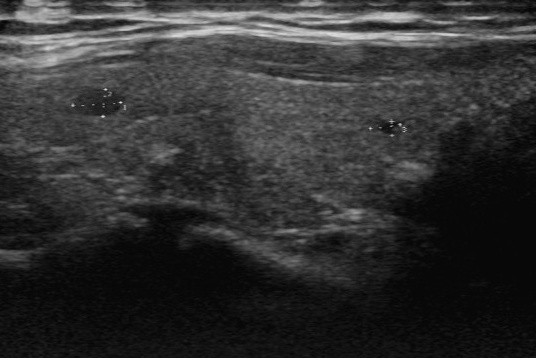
Thyroid sonogram, B-mode.
Calipers have been placed.
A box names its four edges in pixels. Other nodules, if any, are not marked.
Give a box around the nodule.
left=74, top=87, right=124, bottom=117
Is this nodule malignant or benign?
Benign.